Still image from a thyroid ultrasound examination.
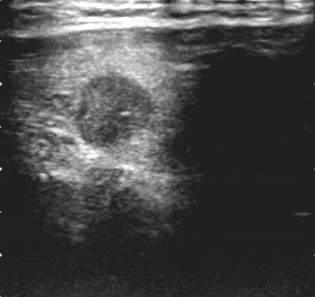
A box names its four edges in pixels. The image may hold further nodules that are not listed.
A nodule is marked at left=68, top=69, right=156, bottom=155. Cytology from needle biopsy was malignant.